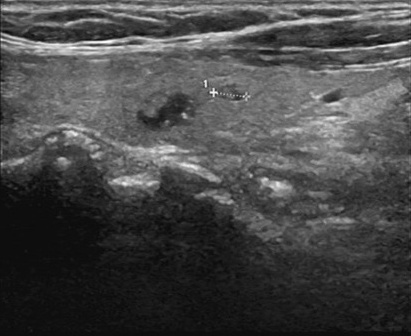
Thyroid sonogram, B-mode.
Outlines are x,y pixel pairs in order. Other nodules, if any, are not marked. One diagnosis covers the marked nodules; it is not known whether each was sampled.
Ultrasound: Two nodules are marked, from left to right: [202,102,196,95,184,91,180,84,170,84,148,90,138,102,134,118,136,123,144,130,167,134,175,128,196,127,203,116]; [250,95,248,91,241,91,238,88,239,85,232,80,214,88,212,94,216,98,228,102,243,102].
Diagnosis: malignant, recorded for the image as a whole.